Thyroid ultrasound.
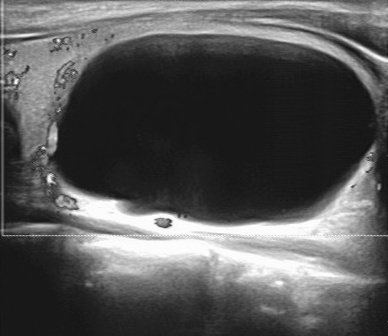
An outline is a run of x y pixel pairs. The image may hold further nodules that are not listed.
Finding: Thyroid nodule: 62 99 48 159 74 191 223 226 321 220 378 138 372 94 352 66 319 48 252 34 155 32 101 43 86 54.
Biopsy outcome: benign.